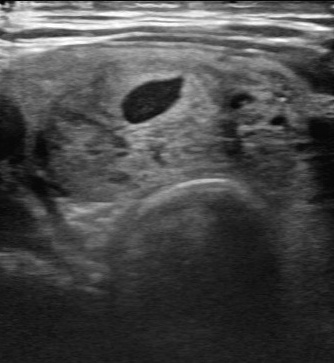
Thyroid sonogram, B-mode.
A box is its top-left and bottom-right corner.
Findings: A focal thyroid nodule is seen at (33, 58), (313, 201).
Cytology: benign.